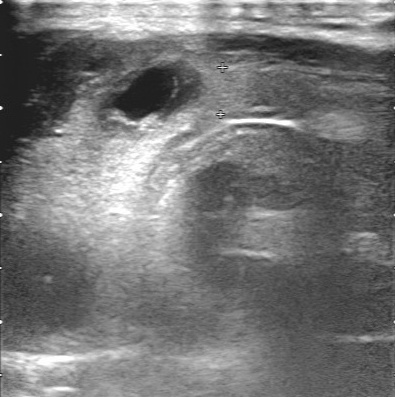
Grey-scale thyroid ultrasound image.
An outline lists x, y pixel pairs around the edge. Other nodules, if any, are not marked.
{"nodules": [{"outline": [191, 70, 183, 61, 143, 62, 124, 70, 104, 89, 97, 102, 97, 113, 101, 123, 107, 131, 113, 132, 139, 131, 163, 124, 175, 114, 186, 95, 191, 82]}], "biopsy": "benign"}